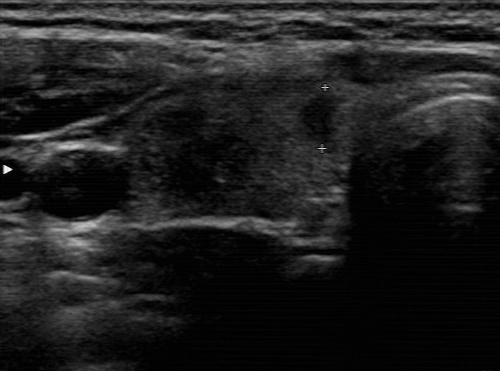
Grey-scale thyroid ultrasound image.
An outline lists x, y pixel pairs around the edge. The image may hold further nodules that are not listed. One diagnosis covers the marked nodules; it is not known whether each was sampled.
{"nodules": [{"outline": [161, 107, 154, 122, 158, 135, 165, 139, 193, 138, 183, 144, 154, 148, 142, 160, 143, 176, 153, 198, 170, 212, 201, 217, 218, 210, 224, 197, 242, 184, 254, 155, 248, 142, 238, 134, 221, 129, 198, 135, 205, 123, 204, 108, 200, 105], "may_hold_touching_nodules": true}, {"outline": [317, 87, 305, 92, 296, 101, 293, 110, 294, 126, 299, 135, 315, 150, 330, 150, 338, 147, 344, 140, 347, 124, 346, 101, 342, 92, 332, 87]}], "recorded_diagnosis": "malignant"}